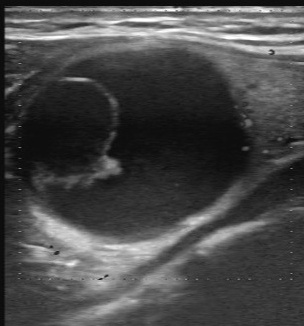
B-mode thyroid ultrasound.
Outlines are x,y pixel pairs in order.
A focal thyroid nodule is seen at [207,59,174,43,89,51,47,72,20,119,17,171,31,202,70,227,125,239,162,235,215,205,256,167,256,142,242,101]. Cytology from needle biopsy was benign.